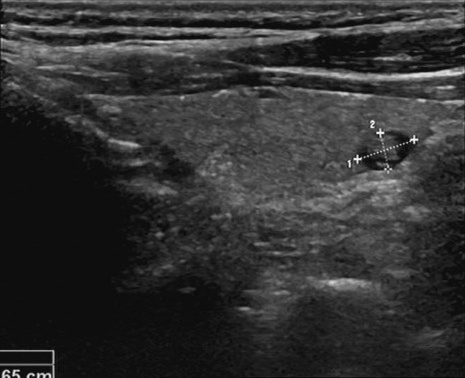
Still image from a thyroid ultrasound examination.
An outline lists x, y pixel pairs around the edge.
A focal thyroid nodule is seen at [414, 137, 402, 131, 381, 130, 370, 132, 362, 142, 359, 157, 362, 163, 368, 169, 380, 171, 393, 168, 403, 163, 410, 157, 417, 143]. Its width is about an eighth of the image's. Malignant on needle biopsy.